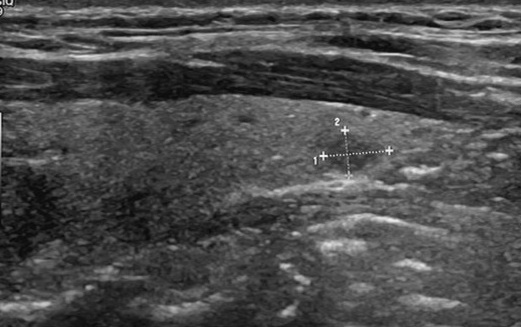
Grey-scale thyroid ultrasound image.
The image carries calipers.
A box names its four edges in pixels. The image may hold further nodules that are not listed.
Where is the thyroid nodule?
left=310, top=130, right=379, bottom=174
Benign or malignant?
Benign.